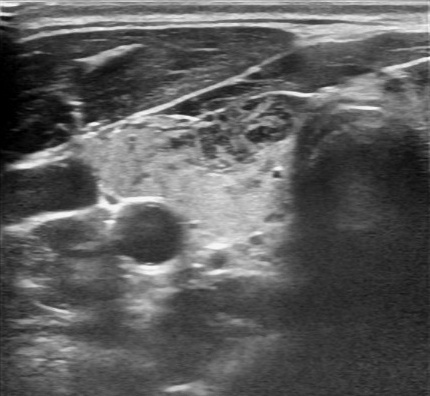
B-mode ultrasound of the thyroid.
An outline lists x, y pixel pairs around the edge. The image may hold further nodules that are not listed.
Location: [300, 107, 296, 98, 276, 95, 229, 103, 171, 134, 170, 146, 190, 165, 205, 169, 232, 165, 284, 140]
Cytology: benign